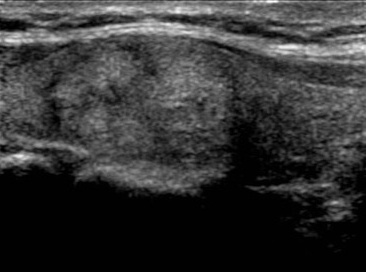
Neck ultrasound showing the thyroid, grey scale.
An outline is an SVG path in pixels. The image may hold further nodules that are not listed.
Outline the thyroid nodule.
M35 83L32 117L45 138L102 165H147L173 172H196L218 156L234 129L242 97L232 57L210 43L188 38H93L69 43L55 53Z
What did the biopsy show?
Needle biopsy: benign.